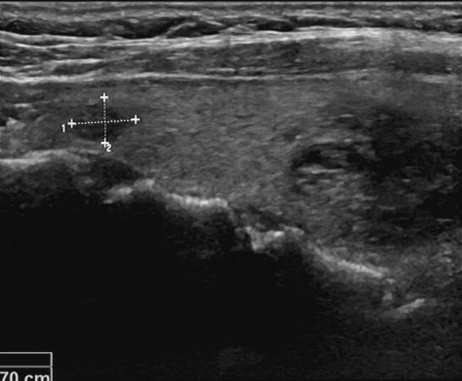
Thyroid sonogram, B-mode.
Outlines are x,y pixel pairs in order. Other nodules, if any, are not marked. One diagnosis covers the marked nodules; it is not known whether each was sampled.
Two nodules are marked, from left to right: [67,124,71,134,82,140,95,143,116,143,128,139,136,131,139,121,134,112,124,106,113,104,92,104,81,107,72,112]; [320,112,291,157,290,184,302,202,360,243,412,249,459,239,462,229,460,121,402,111,375,97,342,97]. One diagnosis is recorded for this image: benign.